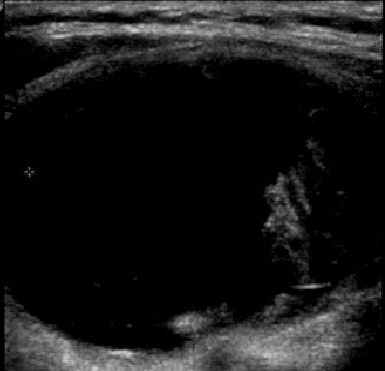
B-mode ultrasound of the thyroid.
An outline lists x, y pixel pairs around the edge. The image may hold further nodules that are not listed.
{"nodules": [{"outline": [357, 78, 295, 50, 174, 39, 87, 52, 28, 79, 9, 123, 6, 291, 38, 327, 84, 346, 148, 354, 312, 316, 351, 293, 371, 268, 375, 113]}], "biopsy": "benign"}